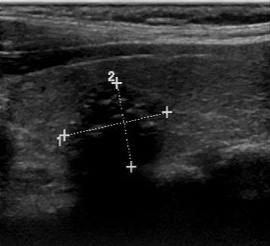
Neck ultrasound showing the thyroid, grey scale.
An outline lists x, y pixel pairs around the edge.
A nodule is marked at [100, 80, 81, 91, 73, 102, 61, 149, 68, 161, 89, 172, 110, 175, 130, 173, 154, 160, 164, 147, 170, 128, 169, 103, 160, 90, 133, 84, 124, 79]. Cytology from needle biopsy was malignant.